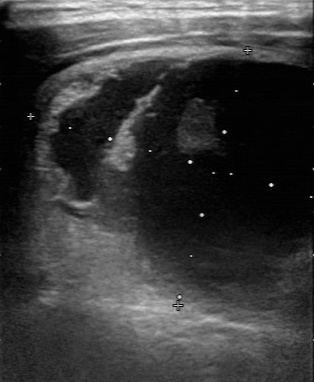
B-mode ultrasound of the thyroid.
Calipers have been placed.
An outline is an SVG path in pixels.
Biopsy-proven benign nodule at M50 92L33 139L59 210L164 298L256 322L314 323L311 65L234 47L129 52L66 76Z.